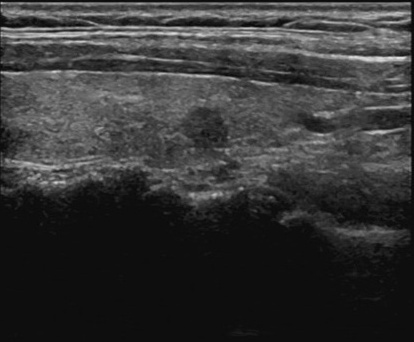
Grey-scale thyroid ultrasound image.
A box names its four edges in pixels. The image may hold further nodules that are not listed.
Nodule: left=180, top=107, right=229, bottom=153
Biopsy result: malignant